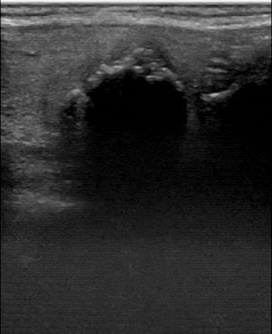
Thyroid sonogram, B-mode.
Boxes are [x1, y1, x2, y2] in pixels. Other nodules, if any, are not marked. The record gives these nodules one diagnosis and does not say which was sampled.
There are two marked nodules (left to right): [61, 43, 192, 132]; [196, 49, 236, 96]. The diagnosis recorded for this image is malignant.